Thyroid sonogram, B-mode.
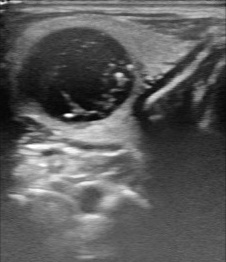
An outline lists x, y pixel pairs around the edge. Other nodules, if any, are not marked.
Ultrasound: A nodule is marked at [81, 26, 52, 29, 41, 36, 28, 49, 21, 74, 21, 93, 43, 114, 71, 125, 97, 123, 111, 117, 131, 102, 136, 85, 136, 70, 127, 48, 106, 34].
Biopsy: benign.